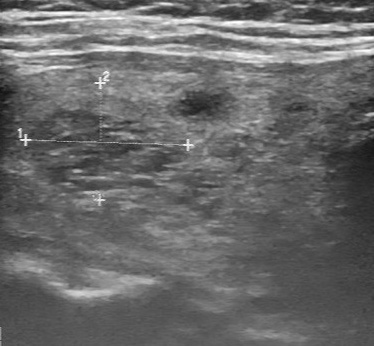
Still image from a thyroid ultrasound examination.
Calipers have been placed.
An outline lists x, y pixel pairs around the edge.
There is a thyroid nodule at [25, 134, 27, 163, 40, 177, 64, 192, 98, 200, 139, 200, 158, 193, 174, 182, 192, 148, 190, 135, 156, 106, 100, 88, 70, 95, 33, 122]. Needle biopsy: benign.